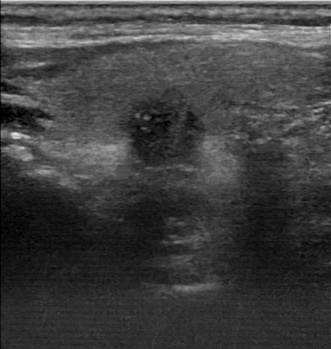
Still image from a thyroid ultrasound examination.
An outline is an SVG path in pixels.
Ultrasound: A nodule is marked at M129 105L123 119L129 138V153L141 164L162 168L200 161L205 148V126L194 111L173 101L147 100Z. It spans about a quarter of the image width.
Biopsy: malignant.